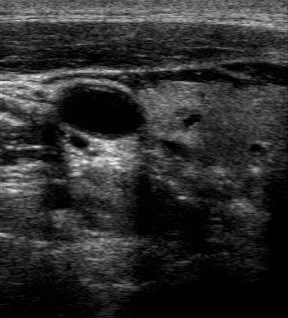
Still image from a thyroid ultrasound examination.
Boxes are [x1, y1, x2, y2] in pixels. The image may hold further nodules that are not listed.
Location: [146, 104, 270, 215]
Diagnosis: benign (for the image as a whole)